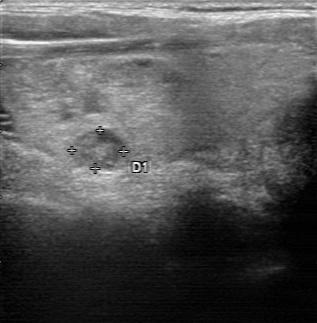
Thyroid sonogram, B-mode.
The image carries calipers.
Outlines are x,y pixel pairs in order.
Biopsy-proven benign nodule at [128,142,119,132,107,129,79,139,72,147,71,159,88,171,111,169,129,162].